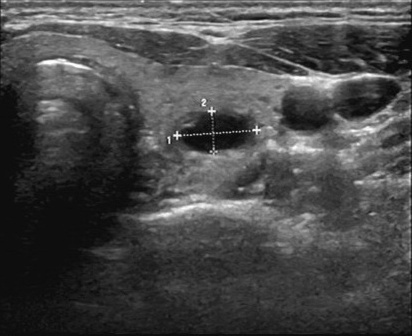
Still image from a thyroid ultrasound examination.
Calipers are visible.
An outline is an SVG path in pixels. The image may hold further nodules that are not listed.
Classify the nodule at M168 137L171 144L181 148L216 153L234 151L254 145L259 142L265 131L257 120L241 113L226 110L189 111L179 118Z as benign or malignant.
It was benign on biopsy.